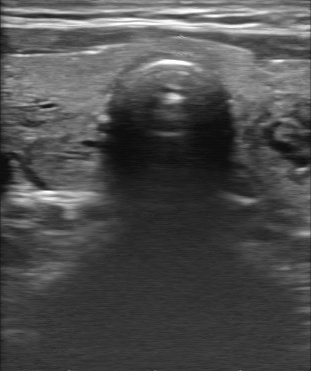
Grey-scale thyroid ultrasound image.
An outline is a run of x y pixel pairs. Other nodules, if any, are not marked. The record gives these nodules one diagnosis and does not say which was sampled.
Ultrasound: There are two marked nodules (left to right): 8 109 9 117 17 124 38 129 51 129 61 124 74 121 81 117 83 114 81 108 70 103 61 95 40 88 34 88 24 93 11 102; 265 80 240 125 240 143 250 153 256 164 270 174 281 187 304 190 311 184 311 93 307 86 296 79.
Diagnosis: benign, recorded for the image as a whole.